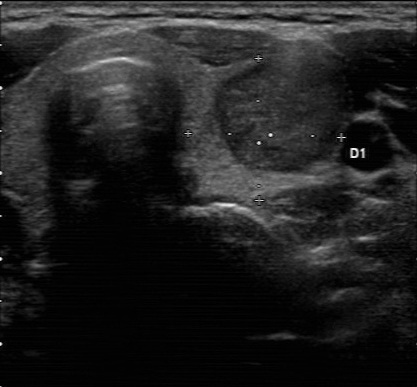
B-mode ultrasound of the thyroid.
Calipers have been placed.
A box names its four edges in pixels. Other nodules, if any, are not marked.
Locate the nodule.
left=214, top=62, right=347, bottom=173
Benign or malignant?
Needle biopsy: benign.